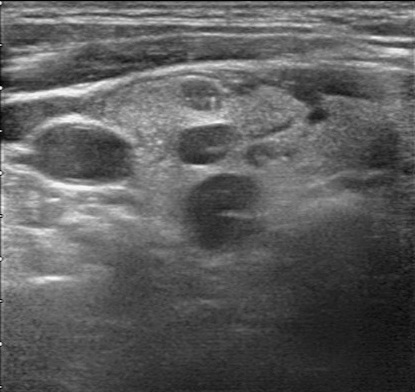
Thyroid sonogram, B-mode.
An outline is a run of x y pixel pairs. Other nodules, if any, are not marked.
Finding: The nodule is at 174 148 179 155 197 161 241 165 280 161 304 147 322 113 310 100 286 90 211 74 189 76 180 86.
Biopsy outcome: benign.